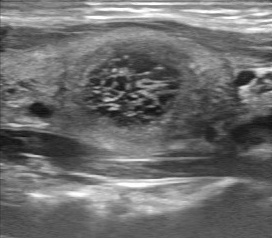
B-mode thyroid ultrasound.
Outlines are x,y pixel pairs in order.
A nodule is marked at [109,54,96,62,86,76,82,90,82,105,103,123,129,130,142,129,174,110,183,85,178,71,146,53]. Benign on needle biopsy.